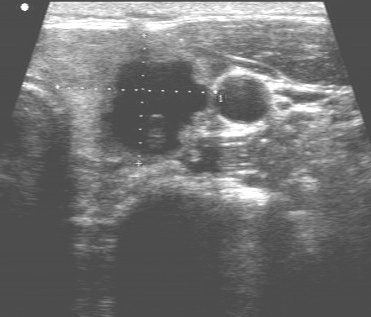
Thyroid sonogram, B-mode.
The image carries calipers.
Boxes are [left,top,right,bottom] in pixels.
There is a thyroid nodule at [102,57,203,159]. Biopsy result: benign.